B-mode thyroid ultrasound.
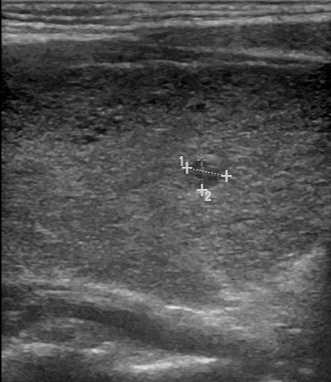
Calipers have been placed.
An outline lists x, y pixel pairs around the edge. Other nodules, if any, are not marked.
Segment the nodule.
[222, 153, 214, 150, 200, 151, 191, 156, 187, 167, 187, 176, 195, 186, 201, 188, 210, 188, 222, 180, 227, 169, 227, 157]
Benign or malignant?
The diagnosis on record is benign.